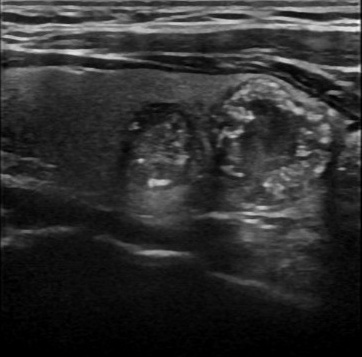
B-mode ultrasound of the thyroid.
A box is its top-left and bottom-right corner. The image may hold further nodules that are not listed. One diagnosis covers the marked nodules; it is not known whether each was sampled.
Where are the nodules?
Two nodules are marked, from left to right: (112, 99), (202, 193); (208, 74), (344, 204).
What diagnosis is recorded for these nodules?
One diagnosis is recorded for this image: malignant.